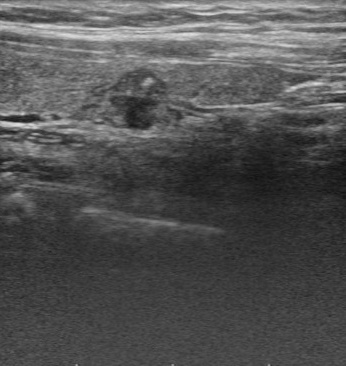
Still image from a thyroid ultrasound examination.
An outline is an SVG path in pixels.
Malignant nodule (needle biopsy): M131 67L125 71L108 89L109 99L124 125L136 130H148L164 112L168 102L170 86L165 79L147 66Z. It spans about a sixth of the image width.